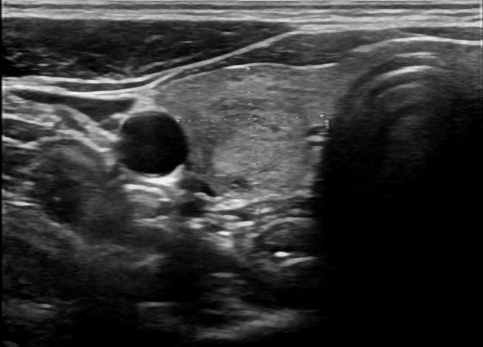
B-mode ultrasound of the thyroid.
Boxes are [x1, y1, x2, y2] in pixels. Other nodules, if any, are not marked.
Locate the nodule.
[178, 72, 333, 202]
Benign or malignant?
It was benign on biopsy.